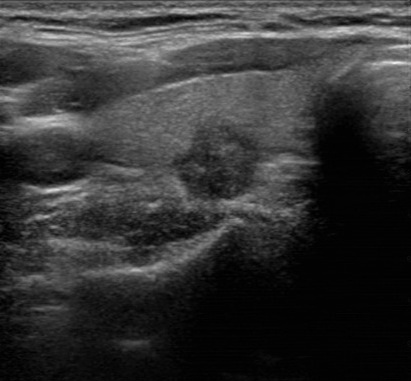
Neck ultrasound showing the thyroid, grey scale.
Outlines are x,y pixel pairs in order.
Malignant nodule (needle biopsy): [200,114,189,122,191,137,188,147,169,157,170,169,189,201,212,204,220,200,240,199,254,184,262,162,262,142,251,132,224,117].